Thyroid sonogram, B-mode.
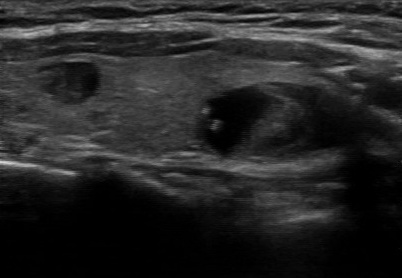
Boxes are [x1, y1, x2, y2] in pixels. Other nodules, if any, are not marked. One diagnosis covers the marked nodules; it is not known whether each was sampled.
There are two marked nodules (left to right): [35, 57, 103, 109]; [194, 80, 361, 166]. The diagnosis recorded for this image is benign.